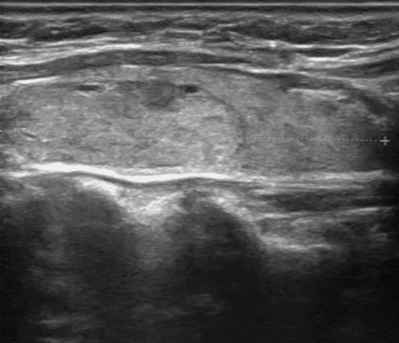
B-mode thyroid ultrasound.
Calipers are visible.
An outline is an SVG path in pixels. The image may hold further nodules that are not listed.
Finding: A nodule is marked at M0 94V143L24 161L47 165L66 162L197 173L229 165L246 151L249 121L202 84L175 83L167 77L30 80Z.
Biopsy outcome: benign.